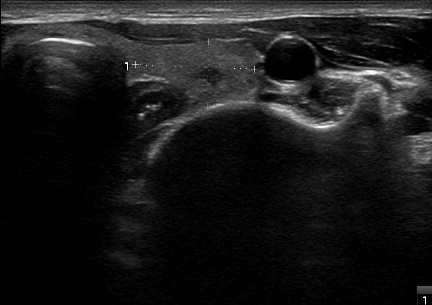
Thyroid sonogram, B-mode.
Calipers are visible.
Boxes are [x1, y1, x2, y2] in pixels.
There is a thyroid nodule at [196, 66, 222, 86]. Recorded diagnosis: benign.